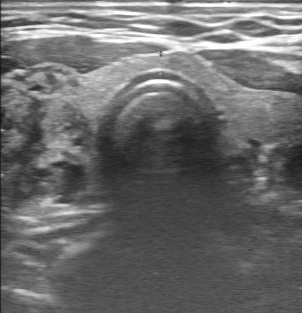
B-mode ultrasound of the thyroid.
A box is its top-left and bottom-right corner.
Nodule: (0, 66), (96, 204)
Biopsy result: benign